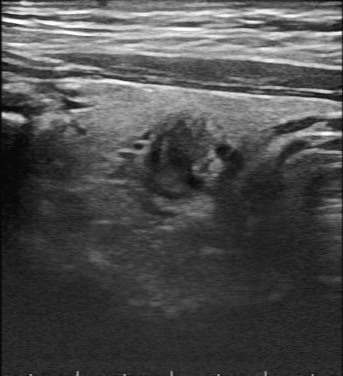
Still image from a thyroid ultrasound examination.
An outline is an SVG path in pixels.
A nodule is marked at M200 107L164 112L97 157L99 177L105 186L125 197L158 234L183 233L210 222L220 212L219 193L245 139L242 130L232 128Z. Biopsy result: malignant.